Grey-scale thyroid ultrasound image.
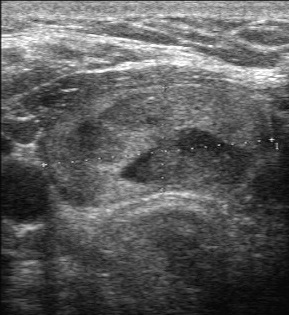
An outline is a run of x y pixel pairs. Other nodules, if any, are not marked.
There is a thyroid nodule at 18 100 53 194 78 216 172 194 235 202 278 168 286 144 280 111 268 96 198 64 144 63 60 75 35 84. Biopsy result: benign.